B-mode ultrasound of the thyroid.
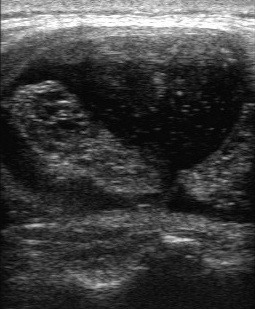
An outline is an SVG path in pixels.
nodule: M243 47L226 32L134 31L40 48L17 64L4 89L0 153L16 181L59 206L88 214L147 211L240 122L248 76Z
biopsy: benign